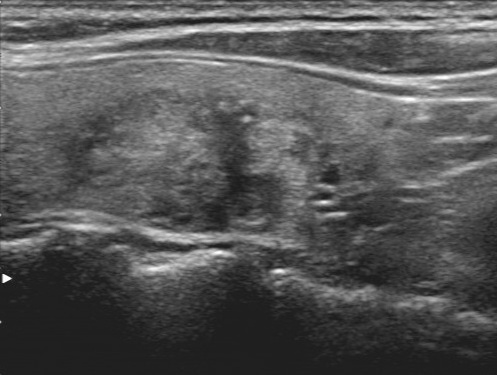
B-mode thyroid ultrasound.
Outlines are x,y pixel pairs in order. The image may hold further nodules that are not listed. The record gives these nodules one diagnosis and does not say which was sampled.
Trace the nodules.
Two nodules are marked, from left to right: [76,131,66,173,72,206,100,217,189,221,226,214,239,183,241,141,230,117,202,94,148,88,116,93,93,107]; [263,116,249,153,247,177,257,188,293,187,310,177,320,161,321,142,316,126,313,123,295,117].
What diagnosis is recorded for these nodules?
The diagnosis recorded for this image is benign.